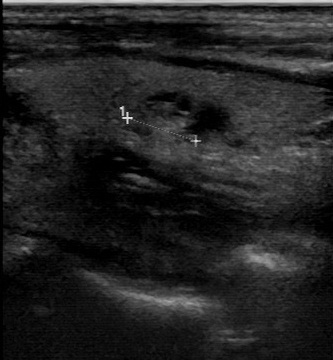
Still image from a thyroid ultrasound examination.
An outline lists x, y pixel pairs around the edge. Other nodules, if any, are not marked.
{"nodules": [{"outline": [110, 97, 117, 122, 149, 138, 179, 147, 220, 152, 238, 151, 248, 154, 256, 149, 258, 140, 255, 134, 237, 129, 227, 108, 215, 101, 157, 84, 122, 87]}], "biopsy": "benign"}